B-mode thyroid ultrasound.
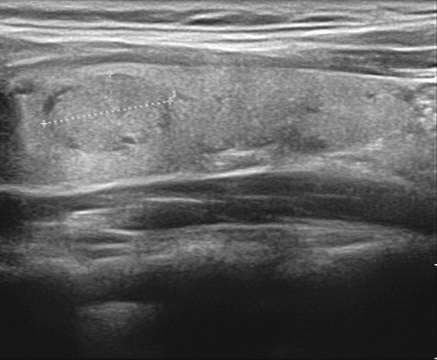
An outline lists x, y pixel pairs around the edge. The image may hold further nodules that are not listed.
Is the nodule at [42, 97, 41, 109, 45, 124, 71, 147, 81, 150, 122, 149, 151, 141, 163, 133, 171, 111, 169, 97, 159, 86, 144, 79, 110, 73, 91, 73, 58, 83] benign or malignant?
Benign.